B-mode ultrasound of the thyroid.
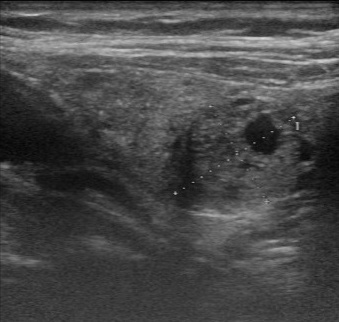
Calipers have been placed.
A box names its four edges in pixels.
Benign nodule (needle biopsy): left=169, top=97, right=298, bottom=218.